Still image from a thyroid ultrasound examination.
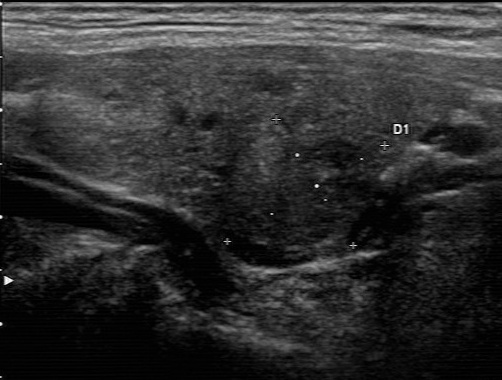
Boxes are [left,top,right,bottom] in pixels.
The nodule is at [224,114,389,263]. Its width is about a third of the image's. Biopsy result: benign.